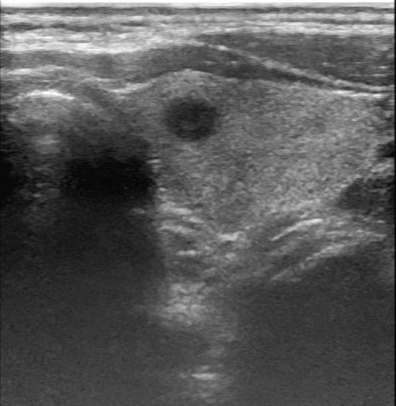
B-mode ultrasound of the thyroid.
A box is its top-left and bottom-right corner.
Benign nodule (needle biopsy): (161, 95), (223, 142).